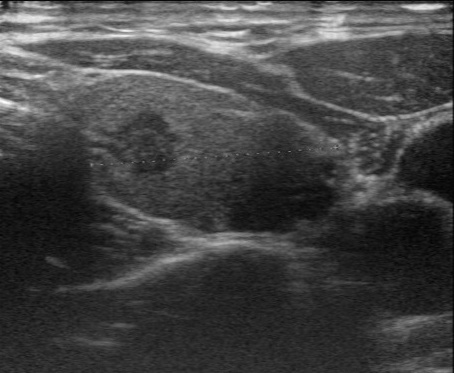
Still image from a thyroid ultrasound examination.
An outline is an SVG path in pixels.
Malignant nodule (needle biopsy): M83 129L85 145L105 152L116 162L115 171L140 182L157 179L171 171L177 165V150L185 142L178 129L171 128L165 111L145 107L126 115L110 130L95 123Z. It spans about a fifth of the image width.